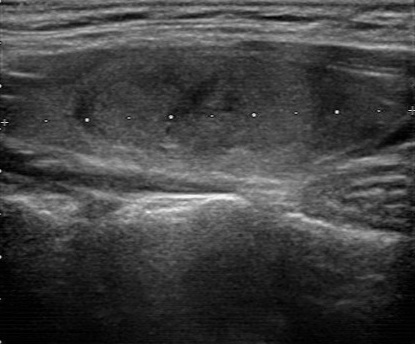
Thyroid sonogram, B-mode.
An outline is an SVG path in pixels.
Finding: A nodule is marked at M75 109L80 126L99 139L181 158L233 162L323 158L388 135L409 112L356 81L240 55L124 66L82 88Z.
Biopsy outcome: benign.